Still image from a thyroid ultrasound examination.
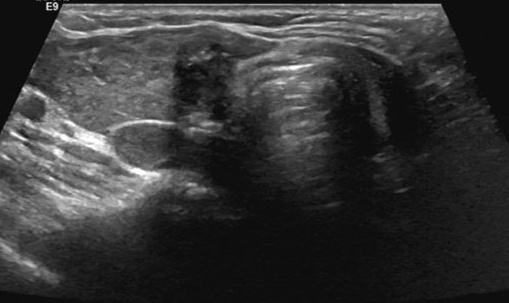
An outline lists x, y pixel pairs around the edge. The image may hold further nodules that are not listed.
nodule: [182, 40, 172, 50, 171, 72, 174, 77, 169, 87, 168, 105, 163, 117, 175, 122, 189, 119, 199, 113, 205, 113, 209, 119, 224, 122, 237, 118, 234, 110, 241, 101, 234, 84, 239, 60, 236, 52, 225, 43]
biopsy: malignant